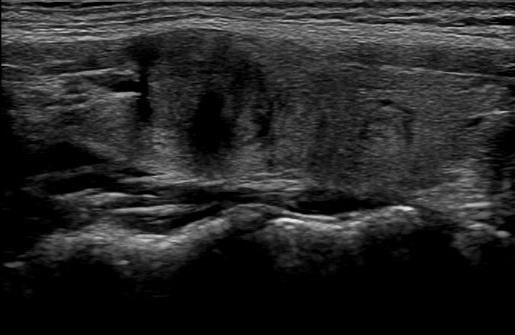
Still image from a thyroid ultrasound examination.
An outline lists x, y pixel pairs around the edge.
There is a thyroid nodule at [167, 38, 154, 48, 145, 66, 144, 143, 152, 155, 169, 165, 198, 176, 230, 175, 254, 159, 272, 141, 276, 133, 272, 86, 258, 60, 226, 37, 189, 33]. Biopsy result: malignant.